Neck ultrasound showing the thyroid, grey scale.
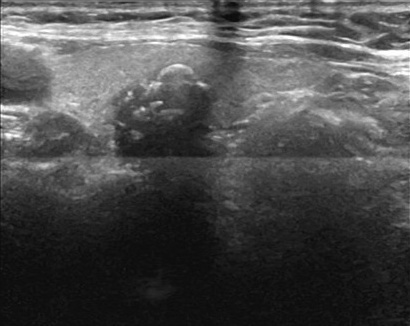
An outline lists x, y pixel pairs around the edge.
Benign nodule (needle biopsy): [209, 87, 194, 70, 178, 62, 148, 72, 127, 84, 116, 97, 112, 111, 117, 119, 141, 132, 186, 129, 198, 124, 206, 116, 210, 102].